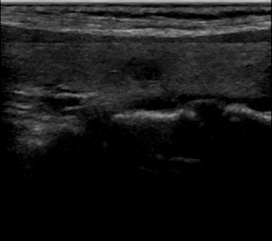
Neck ultrasound showing the thyroid, grey scale.
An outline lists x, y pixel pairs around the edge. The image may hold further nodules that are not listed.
{"nodules": [{"outline": [103, 74, 103, 80, 110, 85, 121, 85, 128, 81, 154, 82, 161, 80, 165, 71, 165, 62, 157, 55, 131, 54, 121, 61, 108, 65]}], "biopsy": "malignant"}